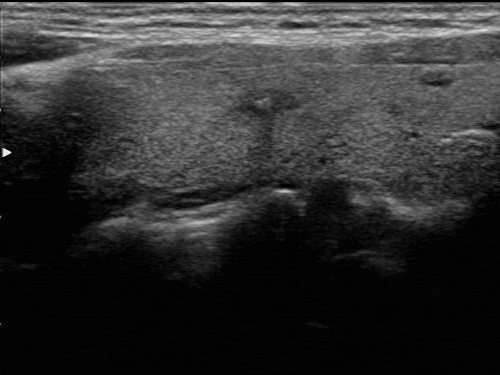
B-mode thyroid ultrasound.
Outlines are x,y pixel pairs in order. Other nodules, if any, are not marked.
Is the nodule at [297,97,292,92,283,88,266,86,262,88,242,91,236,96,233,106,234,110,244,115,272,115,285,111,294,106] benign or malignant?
Benign.